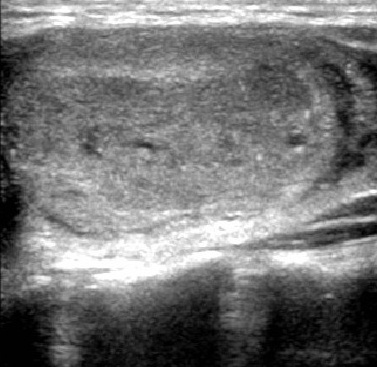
Still image from a thyroid ultrasound examination.
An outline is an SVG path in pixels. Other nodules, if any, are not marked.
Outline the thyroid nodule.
M375 81L348 46L287 22L46 25L26 35L4 82L1 156L24 207L65 239L103 246L177 238L377 192Z
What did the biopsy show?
Malignant.